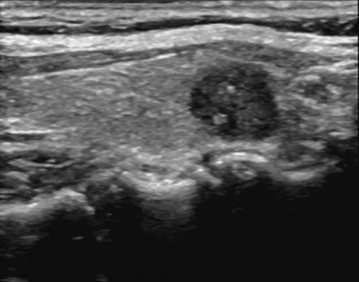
Neck ultrasound showing the thyroid, grey scale.
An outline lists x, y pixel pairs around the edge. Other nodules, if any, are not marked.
{"nodules": [{"outline": [181, 78, 190, 92, 187, 111, 197, 126, 214, 139, 227, 144, 244, 142, 255, 145, 278, 135, 290, 140, 297, 130, 300, 114, 282, 110, 277, 103, 272, 77, 264, 63, 236, 62, 222, 56, 199, 66, 190, 76]}], "biopsy": "malignant"}